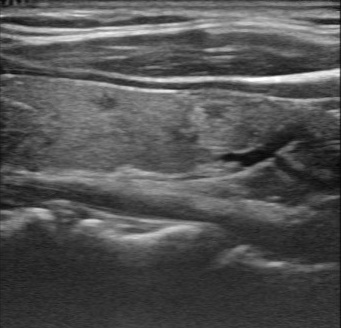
Grey-scale thyroid ultrasound image.
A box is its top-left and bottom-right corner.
Location: (182, 94), (256, 153)
Cytology: benign